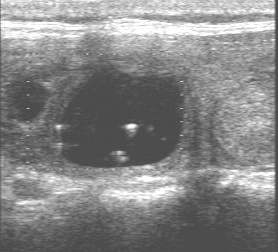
Thyroid sonogram, B-mode.
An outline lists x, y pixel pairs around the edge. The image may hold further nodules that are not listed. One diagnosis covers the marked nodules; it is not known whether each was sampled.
There are three marked nodules (left to right): [40, 77, 22, 78, 5, 83, 2, 112, 3, 118, 21, 128, 45, 118, 47, 91]; [75, 79, 57, 102, 55, 153, 83, 169, 108, 171, 159, 169, 175, 155, 184, 133, 183, 88, 175, 78, 164, 72, 103, 65]; [228, 86, 217, 102, 213, 115, 217, 138, 228, 157, 249, 166, 263, 165, 271, 157, 277, 142, 277, 114, 272, 97, 252, 81]. One diagnosis is recorded for this image: benign.